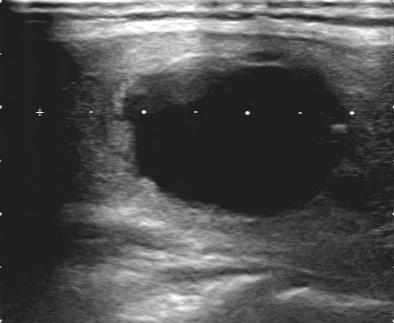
B-mode thyroid ultrasound.
The image carries calipers.
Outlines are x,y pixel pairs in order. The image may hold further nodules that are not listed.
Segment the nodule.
[345,109,315,63,294,52,188,58,164,66,137,84,128,103,126,147,136,173,165,195,227,213,278,212,310,200,341,163]
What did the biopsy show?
Benign on needle biopsy.